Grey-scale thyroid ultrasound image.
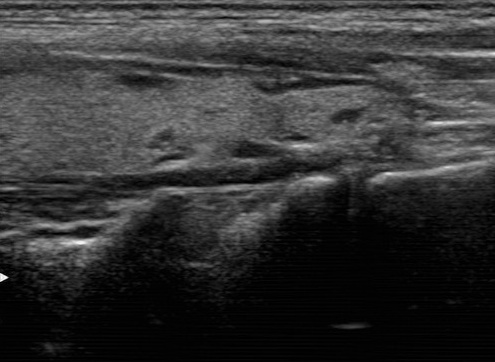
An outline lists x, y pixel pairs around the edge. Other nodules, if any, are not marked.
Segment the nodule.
[404, 103, 389, 90, 372, 84, 348, 81, 276, 89, 260, 97, 256, 112, 267, 129, 299, 142, 369, 145, 383, 142, 394, 134, 404, 117]
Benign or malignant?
It was benign on biopsy.